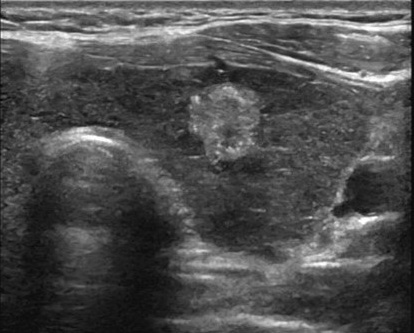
B-mode ultrasound of the thyroid.
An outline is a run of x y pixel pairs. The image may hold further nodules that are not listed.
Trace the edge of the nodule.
254 89 237 88 227 81 200 88 189 99 187 132 200 137 204 156 211 163 240 158 253 149 261 128 263 106 261 97
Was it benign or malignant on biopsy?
Needle biopsy: malignant.